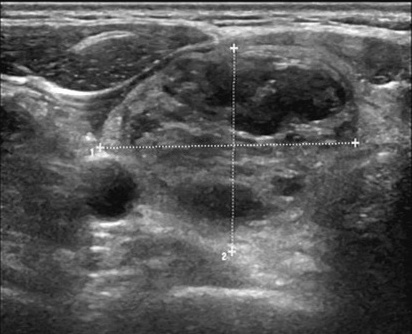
Neck ultrasound showing the thyroid, grey scale.
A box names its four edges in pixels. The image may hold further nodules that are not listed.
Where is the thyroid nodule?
left=113, top=49, right=362, bottom=235
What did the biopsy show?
Needle biopsy: benign.